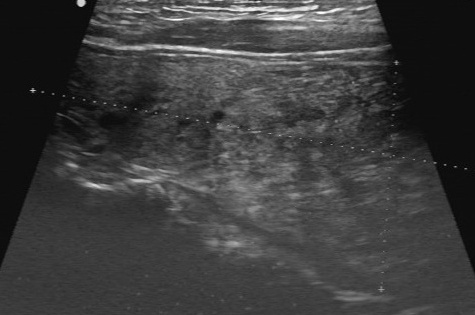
Grey-scale thyroid ultrasound image.
Calipers are visible.
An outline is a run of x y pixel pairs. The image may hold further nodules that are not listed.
Benign nodule (needle biopsy): 417 151 377 79 331 71 302 73 245 92 223 106 207 131 202 160 209 184 245 204 272 211 352 216 410 171. It spans about half of the image width.